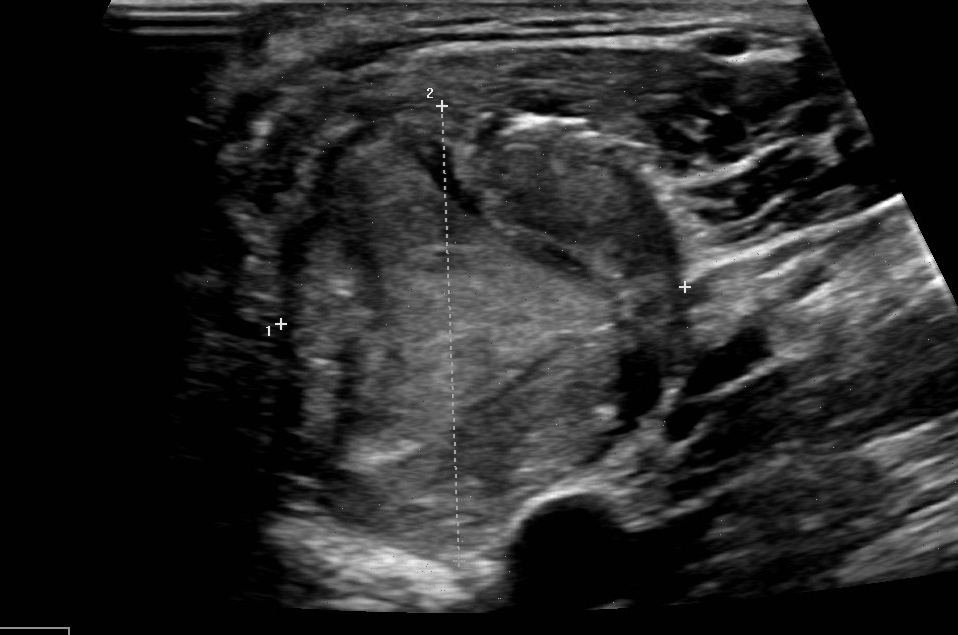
Neck ultrasound showing the thyroid, grey scale.
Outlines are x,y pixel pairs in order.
Findings: A focal thyroid nodule is seen at [632,140,580,119,453,105,395,109,312,144,309,214,275,230,266,504,409,561,455,561,546,491,646,482,697,363,694,316,710,289,705,276,687,281,691,259]. It spans about half of the image width.
Cytology: malignant.